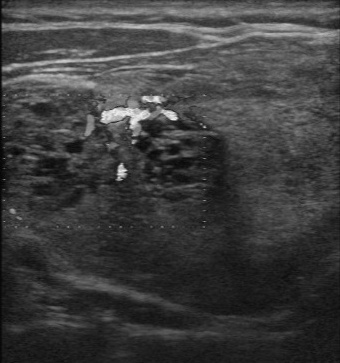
Ultrasound image of the thyroid gland.
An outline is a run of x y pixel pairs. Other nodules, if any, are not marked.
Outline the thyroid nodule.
17 128 13 192 21 208 37 218 77 224 172 221 206 210 216 188 216 139 209 124 188 112 136 102 54 102 32 113
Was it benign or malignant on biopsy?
Biopsy result: benign.